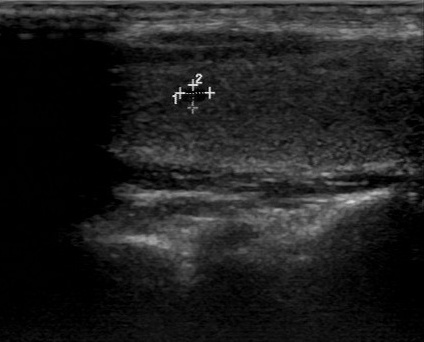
Grey-scale thyroid ultrasound image.
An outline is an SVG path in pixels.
Benign nodule: M206 86L193 83L185 87L179 94V103L187 109H191L193 107H202L208 104L210 101L211 92Z.